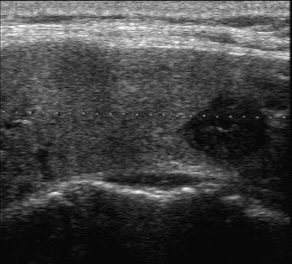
Neck ultrasound showing the thyroid, grey scale.
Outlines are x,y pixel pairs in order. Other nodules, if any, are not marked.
Biopsy-proven malignant nodule at [221,88,172,131,206,161,232,172,244,172,254,159,270,145,274,130,267,111,257,101,242,93]. Its width is about a third of the image's.